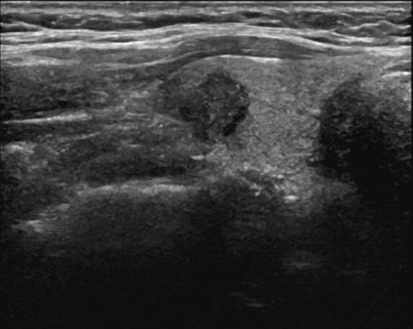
Still image from a thyroid ultrasound examination.
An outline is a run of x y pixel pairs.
There is a thyroid nodule at 220 65 210 69 190 85 178 110 180 120 189 134 209 145 234 132 246 121 251 111 251 94 244 79 239 73. Malignant on needle biopsy.